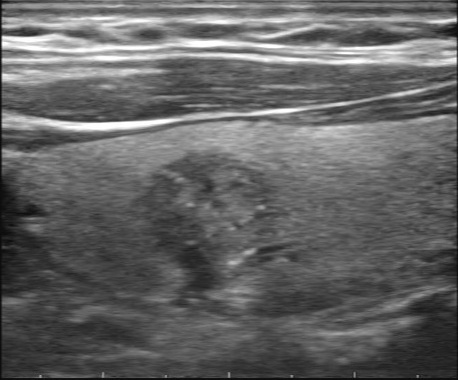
B-mode thyroid ultrasound.
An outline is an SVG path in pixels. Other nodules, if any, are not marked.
Malignant nodule (needle biopsy): M265 162L209 143L157 165L133 189L130 215L152 261L177 272L163 301L168 309L190 310L238 284L302 265L309 245L306 215L284 199Z.